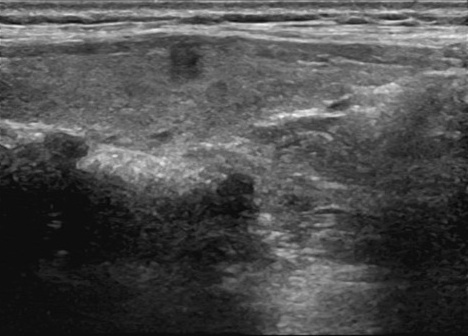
Still image from a thyroid ultrasound examination.
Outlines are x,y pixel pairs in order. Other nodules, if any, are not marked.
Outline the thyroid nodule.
[200,42,181,43,174,46,169,46,167,77,169,84,181,87,196,81,203,83,205,82,208,76,207,64,209,56,202,50]
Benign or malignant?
It is recorded as malignant.